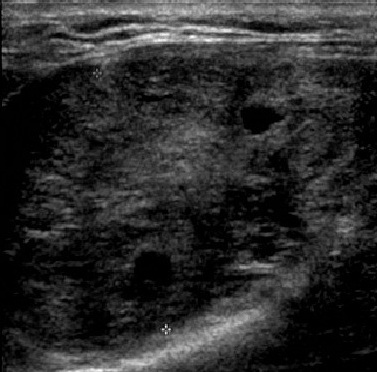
Grey-scale thyroid ultrasound image.
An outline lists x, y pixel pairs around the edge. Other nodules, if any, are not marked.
{"nodules": [{"outline": [293, 90, 251, 58, 175, 45, 65, 65, 33, 82, 7, 128, 3, 280, 18, 332, 79, 346, 159, 338, 286, 262, 306, 209]}], "biopsy": "benign"}